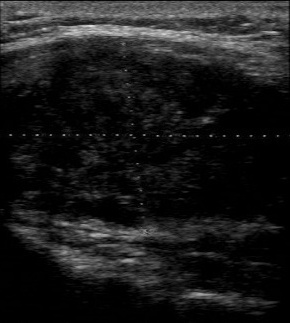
B-mode thyroid ultrasound.
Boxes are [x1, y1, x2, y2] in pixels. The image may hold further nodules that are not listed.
nodule: [0, 31, 290, 239]
biopsy: malignant